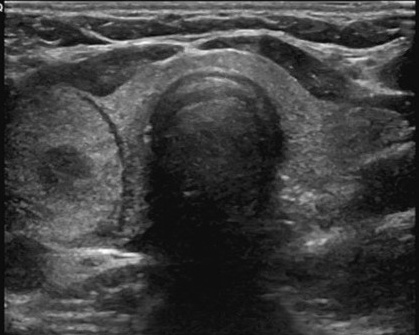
B-mode thyroid ultrasound.
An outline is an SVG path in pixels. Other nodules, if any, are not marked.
Biopsy-proven benign nodule at M21 96L11 112L5 148L6 187L15 215L27 230L39 237L71 243L111 238L119 230L125 211V180L120 141L108 114L75 92L47 89Z.